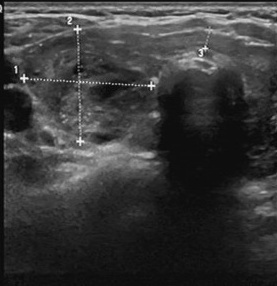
Thyroid sonogram, B-mode.
Calipers have been placed.
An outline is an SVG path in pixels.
The nodule is at M50 35L27 52L23 64V81L49 127L72 144L100 145L125 134L147 105L148 84L141 68L121 48L89 29L61 30Z. Biopsy result: benign.